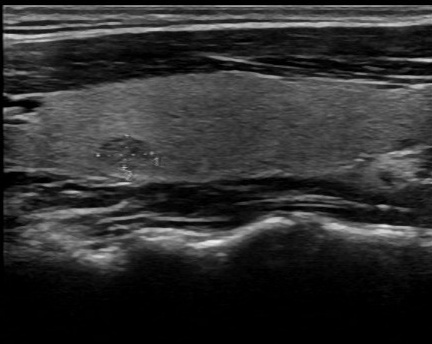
Thyroid sonogram, B-mode.
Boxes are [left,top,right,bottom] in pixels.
A thyroid nodule, benign on biopsy, at [95,135,153,171].